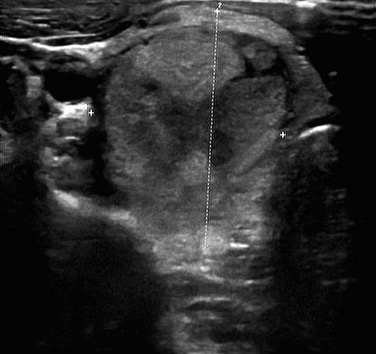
Thyroid sonogram, B-mode.
Calipers are visible.
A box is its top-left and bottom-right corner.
Ultrasound: There is a thyroid nodule at (100, 16), (294, 232).
Biopsy: benign.